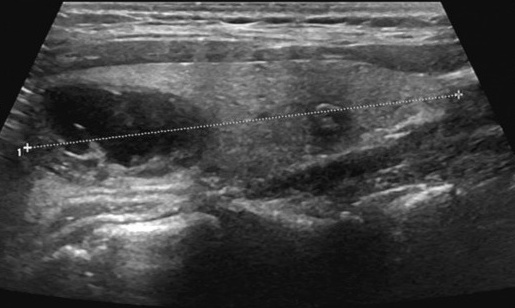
Still image from a thyroid ultrasound examination.
Calipers have been placed.
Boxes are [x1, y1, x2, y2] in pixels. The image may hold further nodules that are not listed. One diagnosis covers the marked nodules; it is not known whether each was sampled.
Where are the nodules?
Two nodules are marked, from left to right: [22, 88, 211, 184]; [307, 100, 351, 132].
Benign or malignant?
One diagnosis is recorded for this image: malignant.